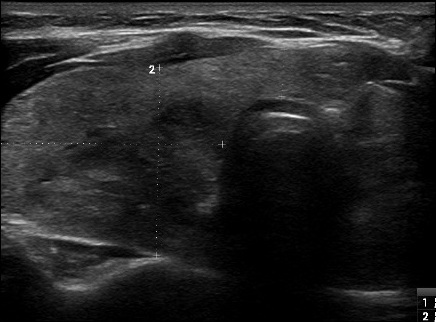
Thyroid sonogram, B-mode.
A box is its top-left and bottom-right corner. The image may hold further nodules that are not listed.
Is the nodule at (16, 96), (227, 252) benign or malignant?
Biopsy result: benign.